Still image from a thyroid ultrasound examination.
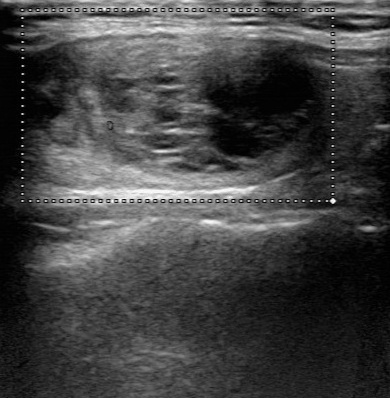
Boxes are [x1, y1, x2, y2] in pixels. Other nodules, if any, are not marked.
{"nodules": [{"box": [27, 33, 329, 184]}], "biopsy": "benign"}